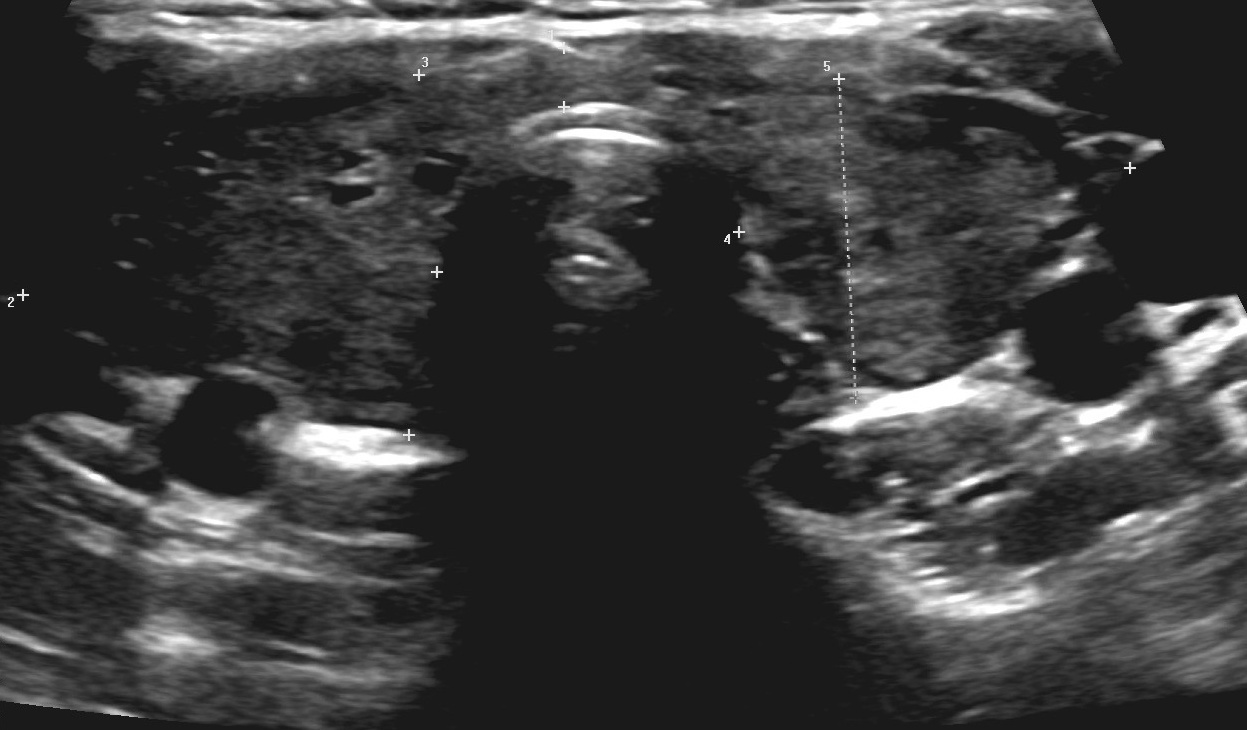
Still image from a thyroid ultrasound examination.
Calipers are visible.
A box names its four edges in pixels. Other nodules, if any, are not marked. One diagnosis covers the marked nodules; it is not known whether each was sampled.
There are two marked nodules (left to right): left=90, top=66, right=447, bottom=394; left=739, top=81, right=1134, bottom=390. The diagnosis recorded for this image is malignant.